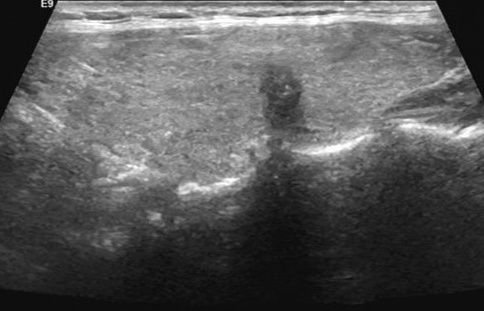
Thyroid sonogram, B-mode.
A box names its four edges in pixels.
A thyroid nodule, malignant on biopsy, at left=256, top=61, right=319, bottom=138.